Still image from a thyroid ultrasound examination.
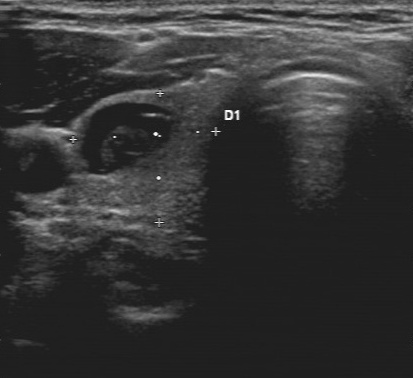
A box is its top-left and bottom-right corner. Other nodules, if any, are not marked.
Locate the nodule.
(81, 101), (175, 176)
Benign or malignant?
Benign.